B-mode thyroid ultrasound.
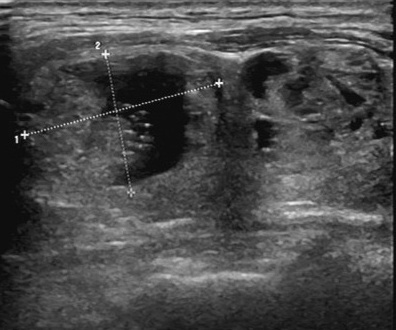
The image carries calipers.
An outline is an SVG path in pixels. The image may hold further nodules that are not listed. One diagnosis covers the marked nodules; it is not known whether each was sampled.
There are two marked nodules (left to right): M199 74L186 63L147 56L107 57L66 69L37 93L21 119V150L33 178L65 198H95L124 193L181 170L197 158L200 150Z; M383 67L365 46L329 41L271 47L247 57L224 55L225 86L238 112L258 123L288 128L348 122L375 110L385 90Z. One diagnosis is recorded for this image: benign.